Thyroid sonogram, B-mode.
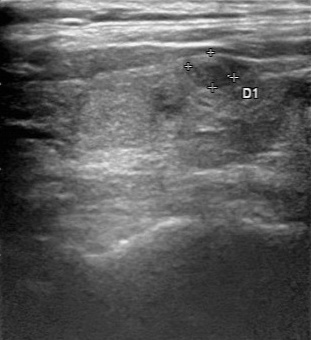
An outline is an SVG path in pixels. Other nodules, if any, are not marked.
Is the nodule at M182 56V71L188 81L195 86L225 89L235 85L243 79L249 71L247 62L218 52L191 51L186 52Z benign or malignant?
Benign.